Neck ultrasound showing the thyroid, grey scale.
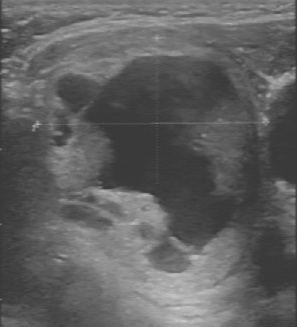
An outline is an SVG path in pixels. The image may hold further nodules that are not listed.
A nodule is marked at M53 81L44 166L60 219L122 240L164 276L200 283L223 278L236 263L253 219L260 126L233 69L187 51L152 49L105 78L67 74Z. It was benign on biopsy.